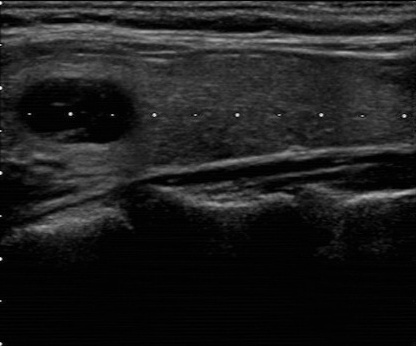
Thyroid sonogram, B-mode.
Calipers are visible.
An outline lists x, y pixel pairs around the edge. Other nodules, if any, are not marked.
nodule: [14, 119, 23, 133, 34, 140, 54, 145, 116, 145, 130, 138, 140, 128, 142, 119, 141, 102, 134, 90, 125, 82, 108, 74, 98, 77, 59, 77, 49, 73, 36, 78, 23, 87]
biopsy: malignant